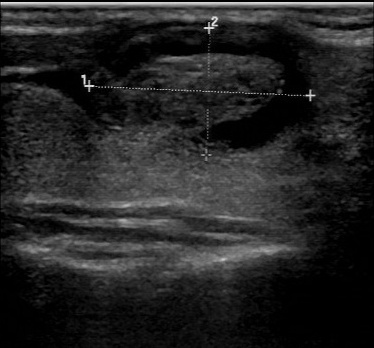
Thyroid sonogram, B-mode.
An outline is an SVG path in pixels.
The nodule is at M91 69L92 117L102 134L127 149L224 150L259 144L303 118L310 101L308 48L279 31L259 26H183L141 32L117 43Z. Needle biopsy: benign.